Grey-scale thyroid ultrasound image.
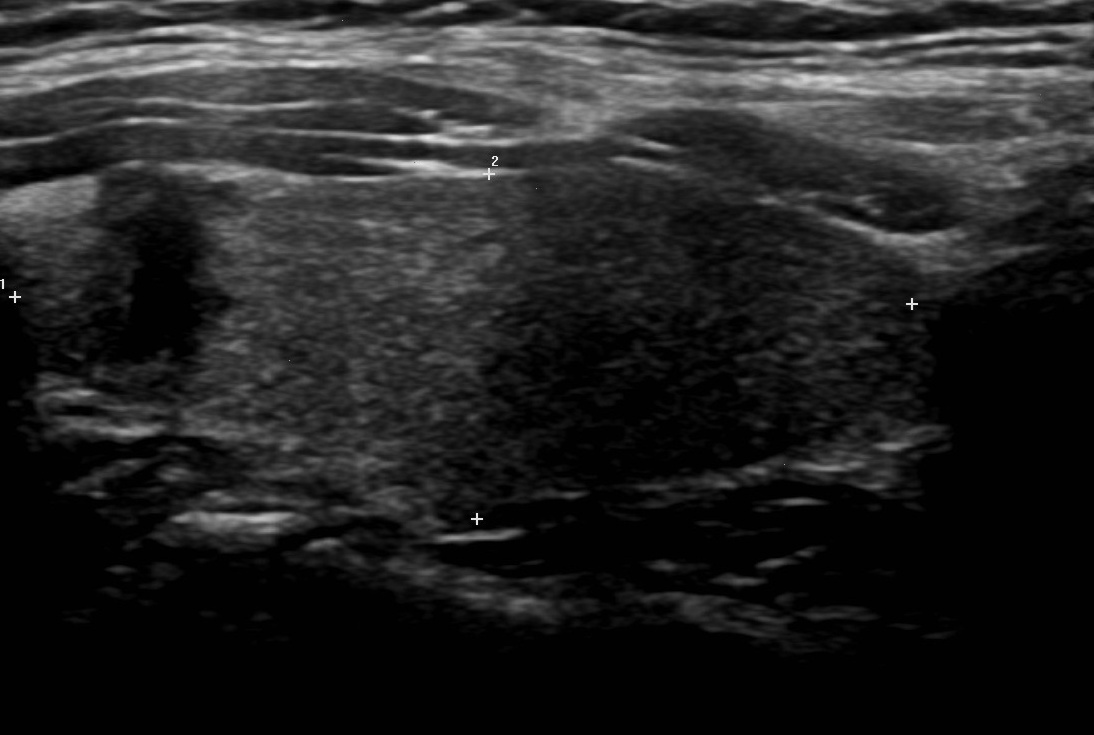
The image carries calipers.
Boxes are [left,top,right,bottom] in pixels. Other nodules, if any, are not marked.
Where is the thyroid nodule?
[72,189,222,376]
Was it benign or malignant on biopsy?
Malignant.